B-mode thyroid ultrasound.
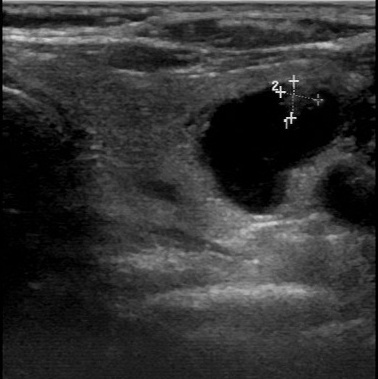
Calipers have been placed.
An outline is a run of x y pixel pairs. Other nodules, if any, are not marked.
A thyroid nodule, benign on biopsy, at 332 88 298 80 270 82 212 100 186 120 185 143 222 204 259 218 276 214 291 175 317 160 338 128 344 105.